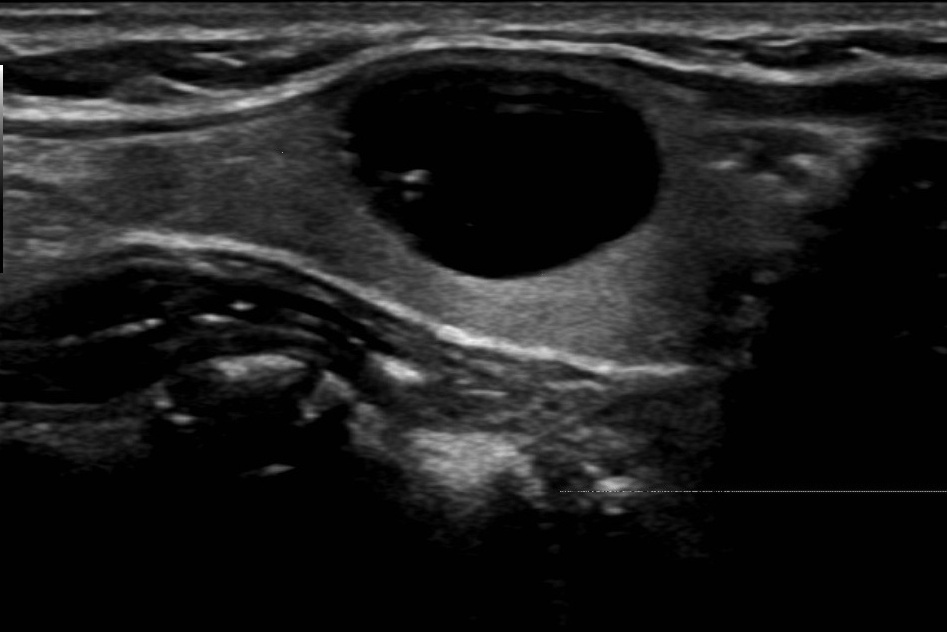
B-mode ultrasound of the thyroid.
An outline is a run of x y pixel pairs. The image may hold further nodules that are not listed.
There is a thyroid nodule at 320 85 315 98 343 190 384 234 435 268 511 282 555 274 656 218 666 177 662 139 610 84 561 68 469 62 347 69. Benign on needle biopsy.